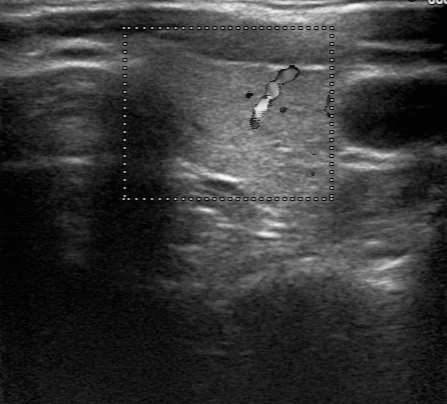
Thyroid ultrasound.
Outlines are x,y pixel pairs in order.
A nodule is marked at [135,69,133,94,153,121,159,153,242,184,276,209,304,211,339,185,349,150,326,73,236,63,173,47,156,51]. Cytology from needle biopsy was benign.